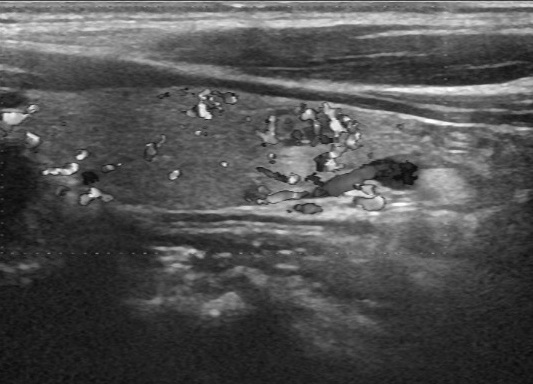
Thyroid ultrasound.
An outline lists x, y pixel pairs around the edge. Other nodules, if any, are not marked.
Finding: Thyroid nodule: [271, 115, 273, 129, 286, 144, 297, 147, 322, 149, 329, 143, 346, 134, 344, 121, 339, 111, 331, 108, 319, 106, 294, 106, 278, 109].
Diagnosis on record: benign, recorded for the image as a whole.